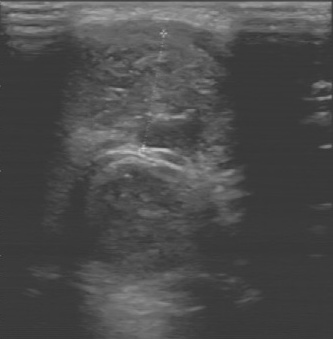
Thyroid sonogram, B-mode.
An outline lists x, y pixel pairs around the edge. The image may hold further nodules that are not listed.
{"nodules": [{"outline": [77, 43, 65, 77, 66, 129, 133, 150, 168, 151, 200, 172, 231, 173, 239, 108, 231, 77, 212, 50, 188, 35, 151, 27, 94, 35]}], "biopsy": "malignant"}